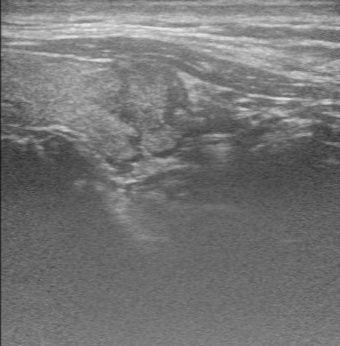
Still image from a thyroid ultrasound examination.
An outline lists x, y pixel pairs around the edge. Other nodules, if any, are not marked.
{"nodules": [{"outline": [166, 60, 118, 53, 97, 67, 78, 69, 81, 98, 130, 130, 125, 132, 126, 143, 104, 158, 111, 167, 109, 173, 116, 179, 137, 175, 152, 161, 189, 155, 198, 147, 201, 135, 210, 135, 212, 119, 202, 97, 191, 96, 178, 67]}], "biopsy": "malignant"}